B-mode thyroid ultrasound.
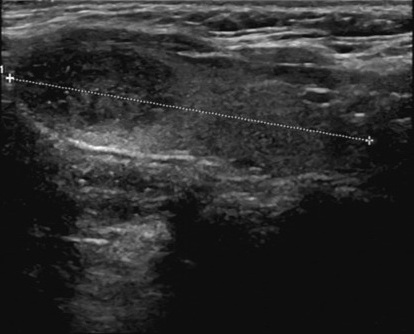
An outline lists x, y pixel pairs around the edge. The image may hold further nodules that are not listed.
Nodule: [8, 59, 10, 90, 31, 121, 68, 139, 95, 146, 130, 144, 142, 133, 169, 124, 184, 98, 180, 73, 150, 53, 136, 38, 66, 34, 29, 43]
Biopsy result: malignant